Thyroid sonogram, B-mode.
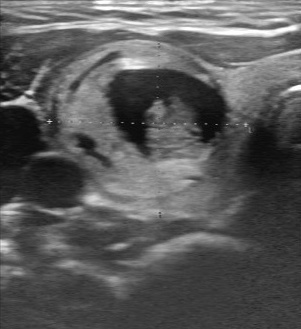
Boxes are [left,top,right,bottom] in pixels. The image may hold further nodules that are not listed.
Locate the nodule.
[43,38,256,206]
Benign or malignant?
Needle biopsy: benign.